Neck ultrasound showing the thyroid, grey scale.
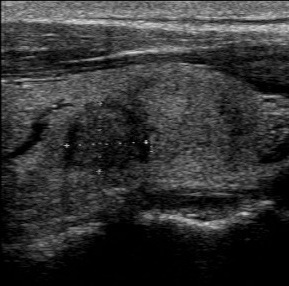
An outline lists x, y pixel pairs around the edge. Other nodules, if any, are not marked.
nodule: [147, 101, 138, 96, 111, 93, 84, 100, 72, 107, 62, 122, 55, 167, 61, 173, 84, 174, 97, 178, 118, 175, 130, 165, 148, 164, 153, 159, 160, 138, 160, 128, 151, 121, 151, 109]
biopsy: malignant